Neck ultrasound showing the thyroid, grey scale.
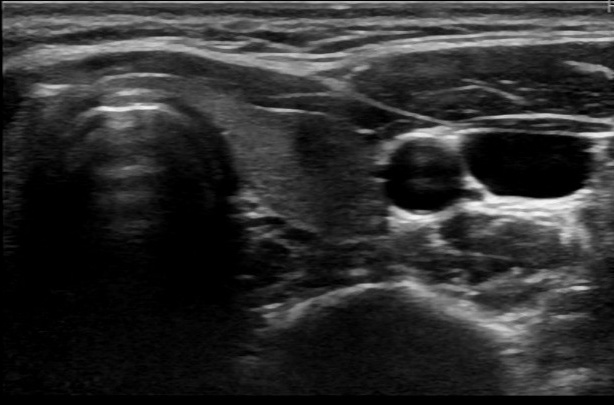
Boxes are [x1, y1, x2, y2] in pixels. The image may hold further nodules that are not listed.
{"nodules": [{"box": [291, 111, 341, 174]}], "recorded_diagnosis": "malignant"}